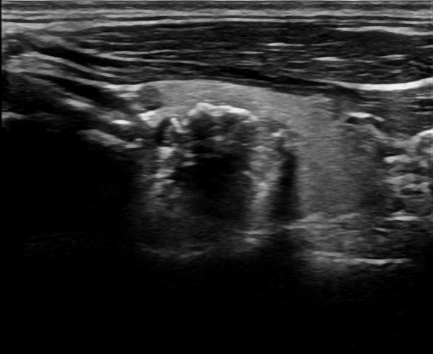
B-mode ultrasound of the thyroid.
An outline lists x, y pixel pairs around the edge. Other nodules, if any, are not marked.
{"nodules": [{"outline": [154, 128, 146, 145, 144, 183, 158, 207, 189, 224, 241, 234, 279, 235, 301, 221, 305, 208, 303, 141, 290, 125, 253, 107, 205, 99, 177, 106]}], "biopsy": "malignant"}